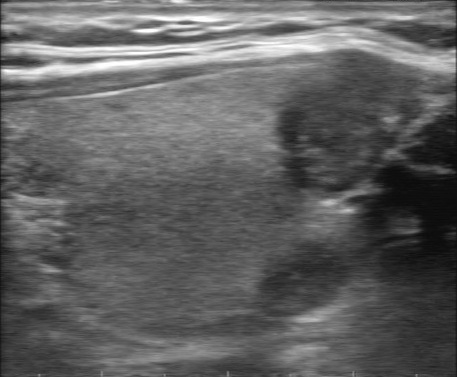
Thyroid sonogram, B-mode.
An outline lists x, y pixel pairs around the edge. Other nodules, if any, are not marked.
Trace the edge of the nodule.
[420, 66, 370, 49, 338, 48, 306, 67, 283, 87, 272, 106, 271, 163, 276, 184, 325, 199, 337, 199, 351, 190, 421, 117, 426, 103, 426, 74]
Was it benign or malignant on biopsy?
Malignant on needle biopsy.